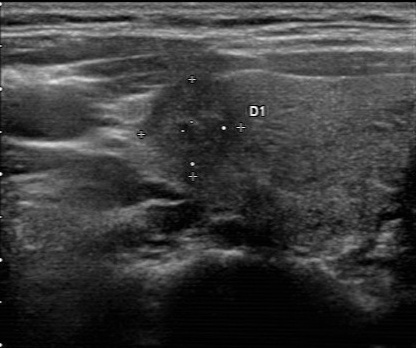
Neck ultrasound showing the thyroid, grey scale.
Calipers are visible.
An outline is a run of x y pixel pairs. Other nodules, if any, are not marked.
Ultrasound: Thyroid nodule: 193 66 153 91 143 101 141 113 134 120 124 122 147 152 153 168 185 193 205 197 229 156 251 128 249 97 245 84 237 79. It spans about a third of the image width.
Biopsy: malignant.